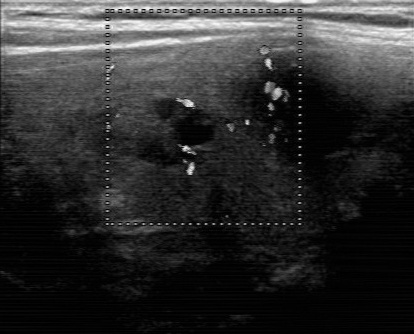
Still image from a thyroid ultrasound examination.
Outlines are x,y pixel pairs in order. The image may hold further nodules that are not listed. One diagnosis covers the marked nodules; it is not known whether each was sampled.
There are two marked nodules (left to right): [86,130,89,144,107,156,134,158,162,165,179,165,190,161,213,140,211,118,193,105,179,101,112,103,91,114]; [268,59,241,83,237,91,234,117,238,130,254,145,287,167,307,172,327,165,345,151,352,137,354,107,340,91,307,67,289,60]. The diagnosis recorded for this image is benign.